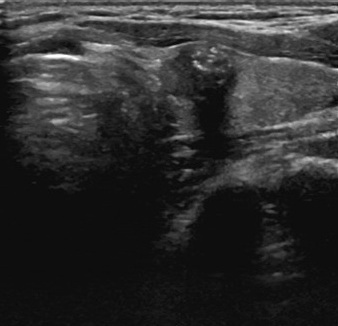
Grey-scale thyroid ultrasound image.
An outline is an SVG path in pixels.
Ultrasound: A focal thyroid nodule is seen at M170 50L160 70L159 84L170 95L197 99L222 98L235 88L244 69V63L238 54L207 41H189Z.
Biopsy: malignant.